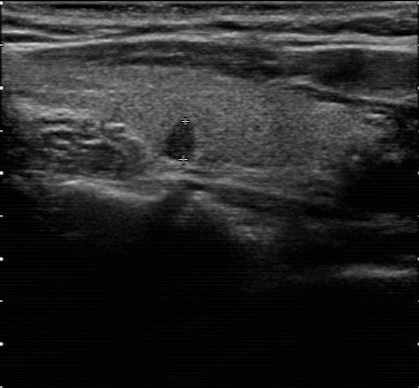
B-mode ultrasound of the thyroid.
Calipers are visible.
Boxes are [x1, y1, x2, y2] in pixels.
A small thyroid nodule at [164, 119, 196, 164], recorded as benign.